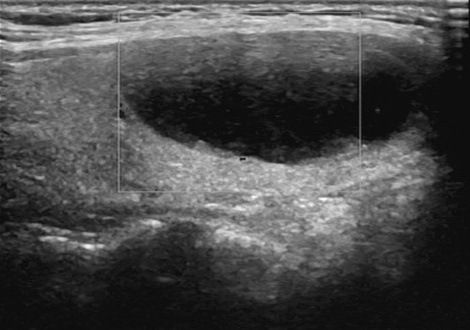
Thyroid ultrasound.
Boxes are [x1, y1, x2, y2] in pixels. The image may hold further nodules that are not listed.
{"nodules": [{"box": [115, 33, 414, 161]}], "biopsy": "benign"}